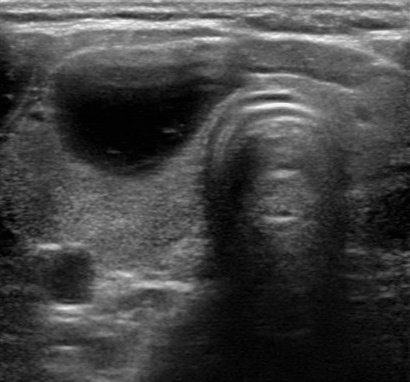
Grey-scale thyroid ultrasound image.
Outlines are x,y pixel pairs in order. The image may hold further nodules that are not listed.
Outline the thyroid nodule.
[233,81,227,76,189,74,114,85,62,83,52,91,53,121,59,139,74,162,118,180,148,183,172,167,212,109,230,94]
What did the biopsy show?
Benign.